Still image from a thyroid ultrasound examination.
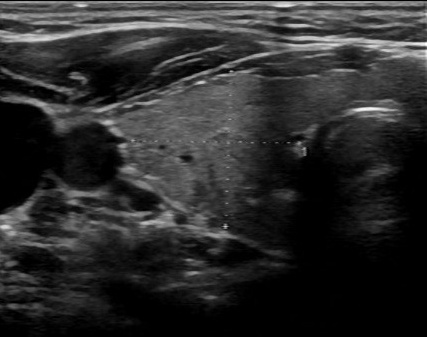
Calipers are visible.
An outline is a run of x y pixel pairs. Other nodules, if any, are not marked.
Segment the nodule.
311 78 265 79 232 70 163 95 155 103 116 111 113 121 125 137 129 163 154 179 167 199 200 215 214 232 231 229 235 216 263 214 268 168 289 138 291 108 313 88
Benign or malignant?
Needle biopsy: benign.